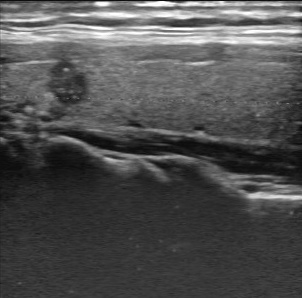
Thyroid sonogram, B-mode.
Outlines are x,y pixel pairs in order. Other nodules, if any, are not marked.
nodule: [68,56,60,58,45,73,43,83,52,98,45,112,39,117,44,122,59,120,68,115,73,106,90,102,92,90,85,72]
biopsy: malignant